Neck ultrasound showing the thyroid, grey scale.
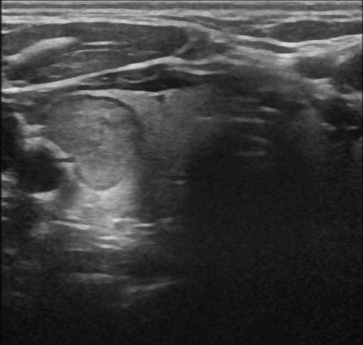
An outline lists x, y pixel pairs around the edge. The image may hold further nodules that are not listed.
{"nodules": [{"outline": [51, 102, 41, 119, 40, 128, 44, 136, 52, 141, 74, 167, 79, 178, 94, 189, 108, 190, 120, 182, 133, 162, 139, 144, 141, 126, 132, 113, 115, 102, 94, 96, 68, 95]}], "biopsy": "benign"}